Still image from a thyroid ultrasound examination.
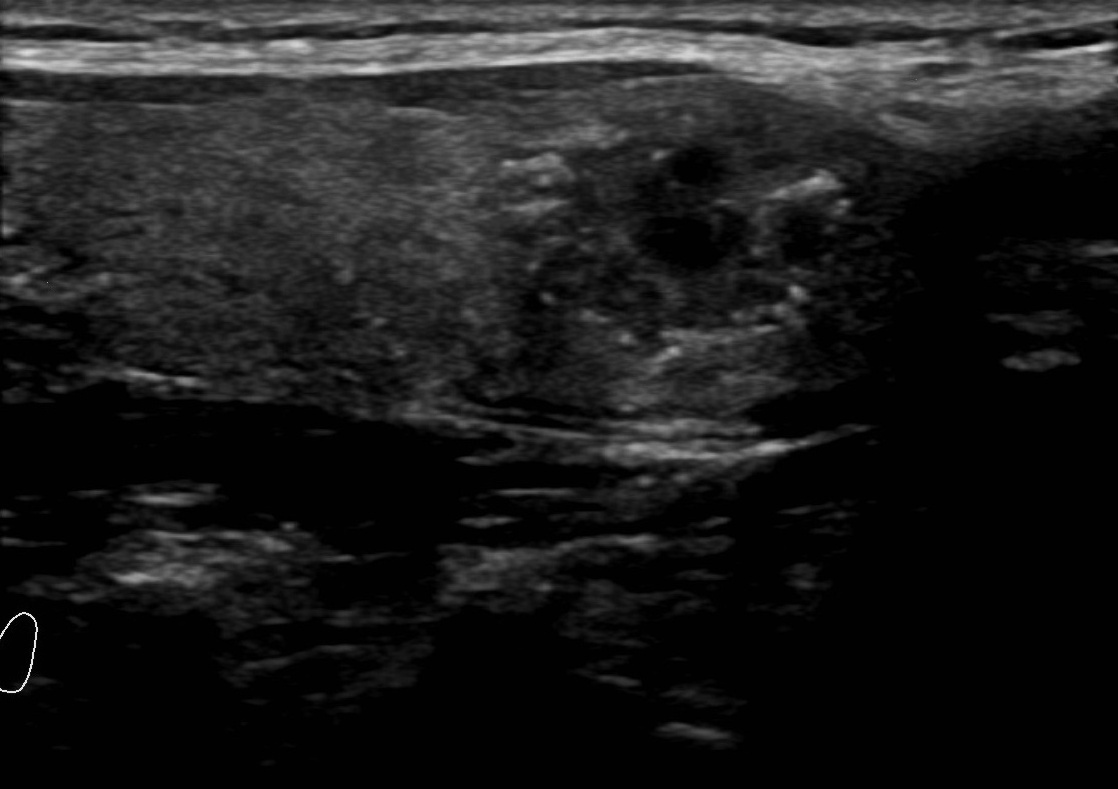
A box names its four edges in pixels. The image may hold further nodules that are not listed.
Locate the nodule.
left=475, top=91, right=863, bottom=368
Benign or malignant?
It was malignant on biopsy.